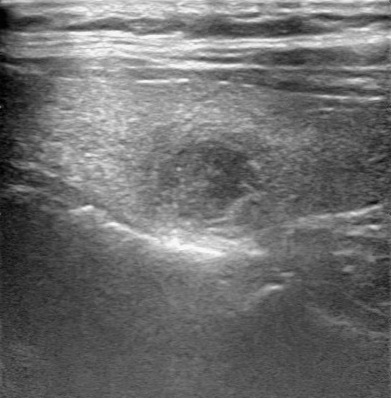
Neck ultrasound showing the thyroid, grey scale.
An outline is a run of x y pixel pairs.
The nodule is at 160 159 155 178 156 194 169 210 190 220 236 218 255 209 262 196 263 176 258 162 250 154 224 140 209 139 189 143. Benign on needle biopsy.